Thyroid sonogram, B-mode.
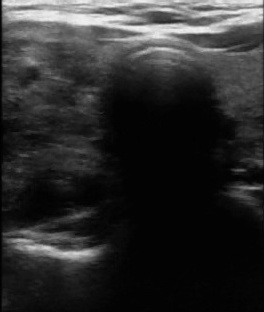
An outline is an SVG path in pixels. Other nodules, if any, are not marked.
Findings: There is a thyroid nodule at M102 50L49 37L0 39V233L101 203L104 117L115 65L113 57Z.
Cytology: benign.